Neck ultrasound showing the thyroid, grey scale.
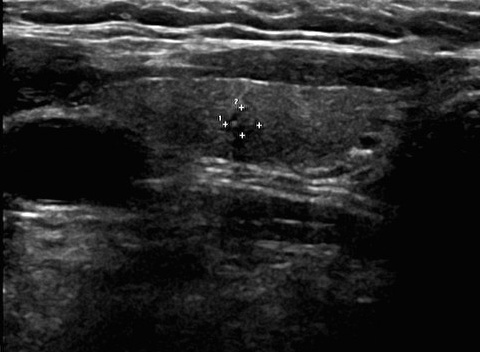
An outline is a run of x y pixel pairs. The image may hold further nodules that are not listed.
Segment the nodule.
226 116 224 121 224 129 234 137 244 138 253 136 259 130 260 124 258 119 252 112 248 110 233 110
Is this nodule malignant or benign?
Malignant.